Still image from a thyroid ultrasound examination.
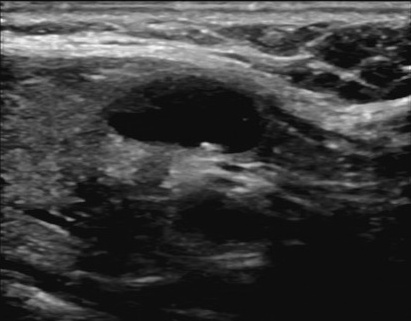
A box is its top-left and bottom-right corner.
nodule: (95, 74), (277, 158)
biopsy: benign